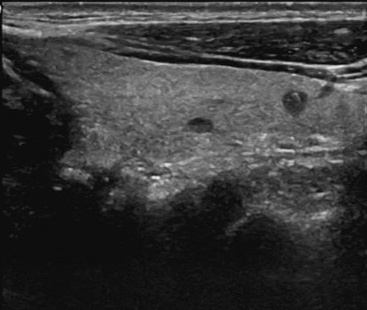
Neck ultrasound showing the thyroid, grey scale.
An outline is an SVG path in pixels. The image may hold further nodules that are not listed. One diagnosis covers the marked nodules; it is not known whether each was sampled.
Location 1: M187 120L189 135H204L211 133V121L197 115Z
Location 2: M288 92L286 96L287 110L295 114L309 107V94L295 91Z
Diagnosis: benign (for the image as a whole)